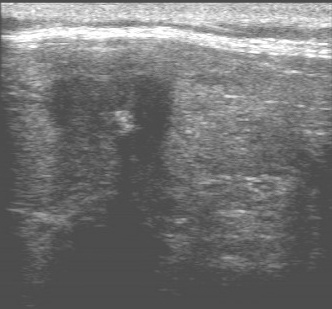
Thyroid sonogram, B-mode.
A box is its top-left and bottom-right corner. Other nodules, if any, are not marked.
Ultrasound: A focal thyroid nodule is seen at (36, 69), (187, 229). It spans about half of the image width.
Biopsy: malignant.